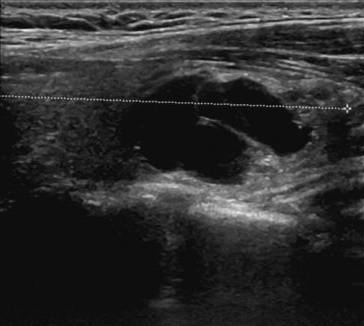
Neck ultrasound showing the thyroid, grey scale.
Calipers are visible.
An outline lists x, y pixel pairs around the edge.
Benign nodule (needle biopsy): [114, 123, 115, 147, 131, 164, 166, 178, 244, 184, 289, 169, 307, 159, 327, 136, 327, 116, 318, 101, 282, 79, 218, 63, 170, 68, 144, 79, 126, 96].